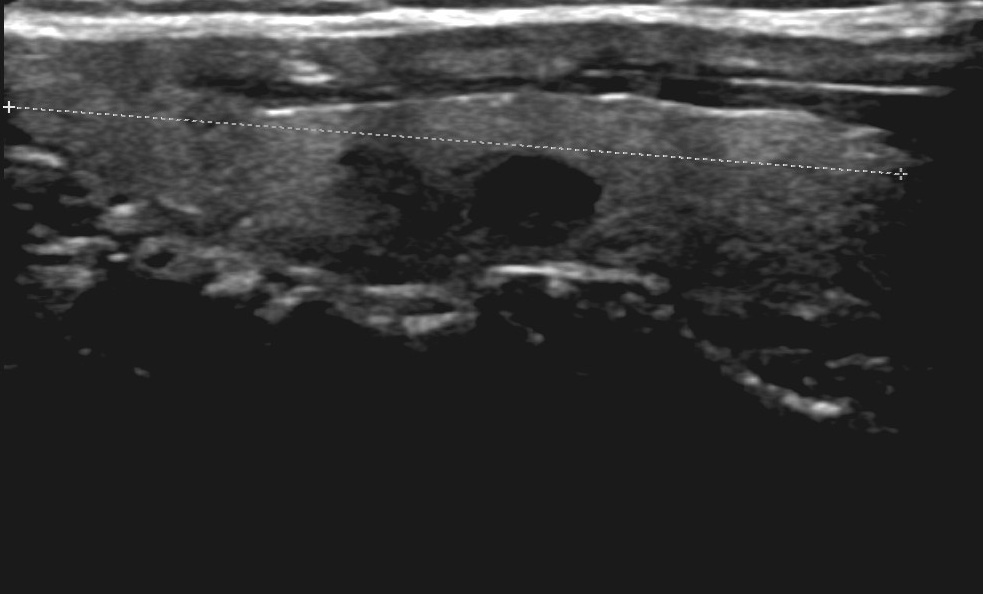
B-mode thyroid ultrasound.
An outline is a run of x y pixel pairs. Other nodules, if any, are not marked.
Benign nodule (needle biopsy): 469 185 469 217 483 238 522 249 563 245 587 233 607 217 614 194 602 174 538 148 509 150 480 163.